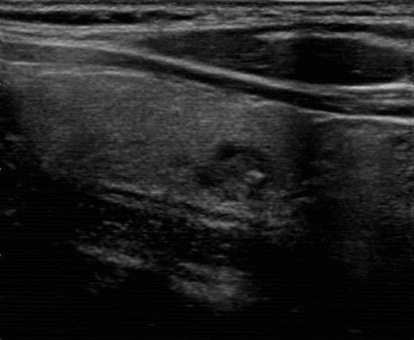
Still image from a thyroid ultrasound examination.
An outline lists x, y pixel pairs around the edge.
A nodule is marked at [195, 167, 197, 177, 202, 184, 217, 195, 233, 201, 251, 201, 264, 198, 274, 192, 280, 182, 275, 161, 255, 149, 222, 146, 201, 156]. Its width is about a fifth of the image's. Needle biopsy: benign.